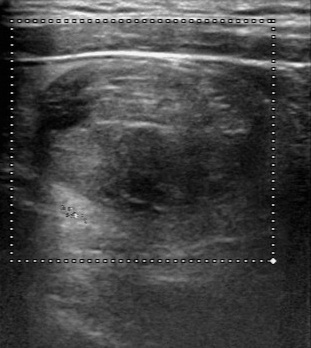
Ultrasound image of the thyroid gland.
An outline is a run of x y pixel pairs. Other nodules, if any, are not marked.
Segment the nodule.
34 93 23 130 28 166 115 217 181 247 242 249 276 231 288 216 297 176 296 134 289 115 241 76 206 61 89 59 68 66
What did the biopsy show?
Benign.